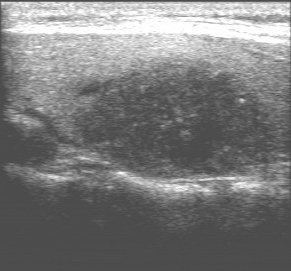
B-mode ultrasound of the thyroid.
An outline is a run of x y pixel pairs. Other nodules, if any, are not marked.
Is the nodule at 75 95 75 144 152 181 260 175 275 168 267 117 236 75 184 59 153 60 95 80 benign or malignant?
Malignant.